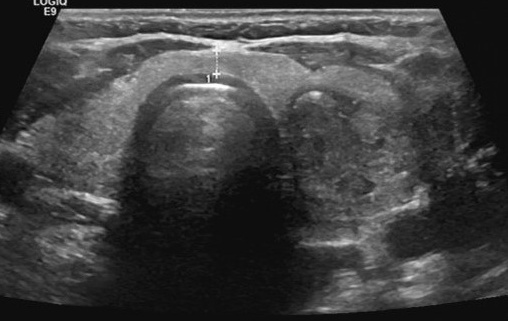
B-mode ultrasound of the thyroid.
The image carries calipers.
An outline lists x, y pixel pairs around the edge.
nodule: [293, 87, 279, 125, 288, 137, 289, 173, 305, 220, 312, 225, 359, 224, 417, 200, 426, 170, 421, 116, 348, 87, 321, 82]
biopsy: benign